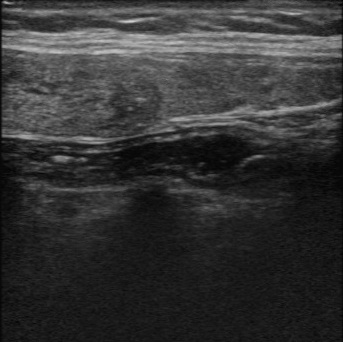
Thyroid sonogram, B-mode.
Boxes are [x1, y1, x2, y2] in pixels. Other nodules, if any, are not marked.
{"nodules": [{"box": [94, 74, 165, 138]}], "biopsy": "malignant"}